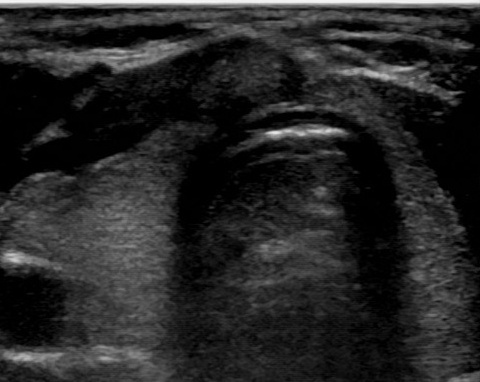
Thyroid sonogram, B-mode.
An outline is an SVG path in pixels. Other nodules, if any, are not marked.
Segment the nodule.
M363 74L301 61L240 32L125 70L93 73L70 97L54 133L20 151L7 192L42 215L96 209L115 198L143 207L167 204L217 126L368 96Z
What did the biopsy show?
Malignant.